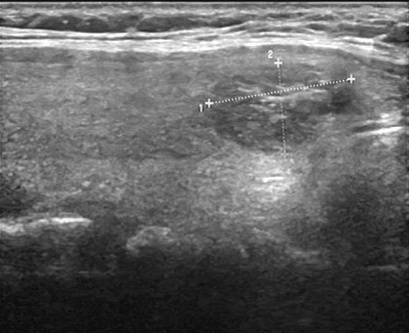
Thyroid sonogram, B-mode.
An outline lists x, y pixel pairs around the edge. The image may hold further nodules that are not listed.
A thyroid nodule, benign on biopsy, at [365, 96, 354, 77, 326, 63, 273, 64, 244, 73, 220, 86, 212, 99, 212, 121, 216, 133, 252, 151, 287, 156, 308, 145, 331, 119, 363, 111]. Its width is about two fifths of the image's.